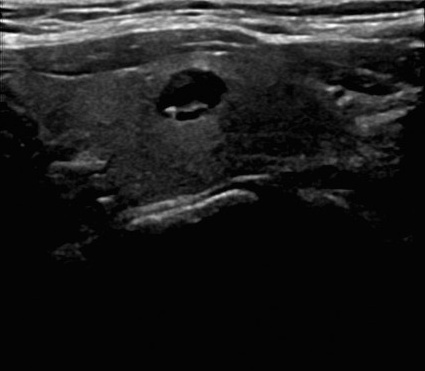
Grey-scale thyroid ultrasound image.
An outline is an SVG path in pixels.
Finding: Thyroid nodule: M227 88L222 78L217 73L196 67L181 68L173 72L165 80L154 101L155 110L158 116L166 119L193 120L205 117L218 108Z. It spans about a sixth of the image width.
Biopsy outcome: benign.